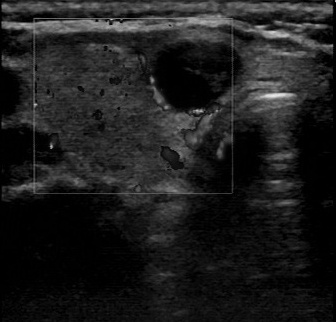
Ultrasound image of the thyroid gland.
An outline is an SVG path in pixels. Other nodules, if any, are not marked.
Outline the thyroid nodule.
M153 48L149 63L150 94L166 113H197L213 109L233 92L241 74L243 54L208 39L167 37Z
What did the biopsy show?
Cytology from needle biopsy was benign.